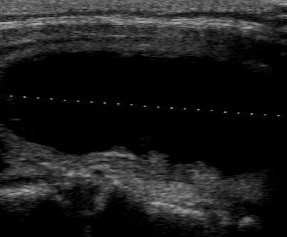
B-mode ultrasound of the thyroid.
The image carries calipers.
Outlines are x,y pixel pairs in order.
nodule: [0,73,0,123,25,142,101,157,181,183,279,181,287,80,264,60,201,46,66,43,18,52]
biopsy: benign